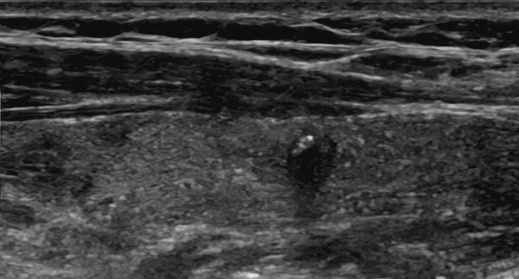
Grey-scale thyroid ultrasound image.
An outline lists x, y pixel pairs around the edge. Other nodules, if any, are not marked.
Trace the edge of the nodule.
[307, 124, 299, 133, 292, 136, 288, 141, 284, 150, 287, 161, 289, 164, 298, 169, 308, 171, 324, 170, 330, 167, 338, 158, 337, 143, 329, 135, 324, 127, 320, 125]
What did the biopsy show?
It was malignant on biopsy.